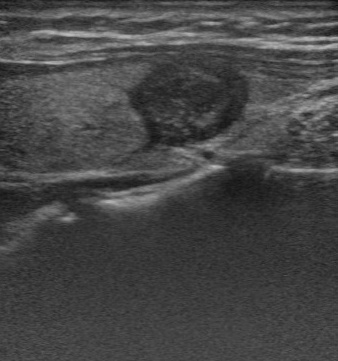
B-mode thyroid ultrasound.
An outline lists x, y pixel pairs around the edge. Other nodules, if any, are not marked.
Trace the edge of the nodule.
[121, 88, 128, 96, 132, 113, 145, 129, 143, 140, 129, 150, 133, 155, 146, 155, 158, 146, 194, 150, 220, 135, 228, 136, 235, 125, 245, 120, 251, 97, 251, 81, 236, 58, 202, 52, 160, 52, 148, 61, 138, 82]
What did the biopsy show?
Malignant.